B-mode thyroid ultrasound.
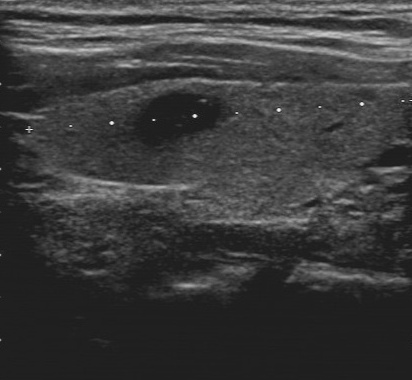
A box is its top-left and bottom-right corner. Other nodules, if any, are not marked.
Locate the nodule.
(137, 91), (237, 146)
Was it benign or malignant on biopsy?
Benign.